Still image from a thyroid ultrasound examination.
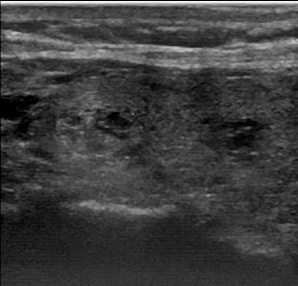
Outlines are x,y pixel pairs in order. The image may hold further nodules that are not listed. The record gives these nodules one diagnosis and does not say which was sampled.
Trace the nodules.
A lobed area that may be several touching nodules is marked at [0,90,4,154,44,177,98,183,144,170,179,204,242,215,290,214,298,206,298,94,268,73,216,71,198,80,77,64,47,68].
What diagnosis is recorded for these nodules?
One diagnosis is recorded for this image: malignant.